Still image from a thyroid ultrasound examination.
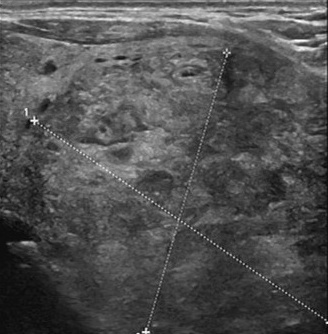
Calipers are visible.
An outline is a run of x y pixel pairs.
Benign nodule (needle biopsy): 31 119 26 184 42 262 70 317 126 334 319 330 326 134 312 75 250 45 160 43 81 73.